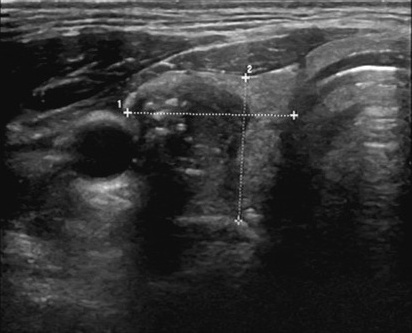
Grey-scale thyroid ultrasound image.
Calipers are visible.
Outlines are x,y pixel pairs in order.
Biopsy-proven malignant nodule at [246,99,211,84,186,85,149,93,128,111,137,130,163,156,190,169,216,165,236,150,246,135,252,117].